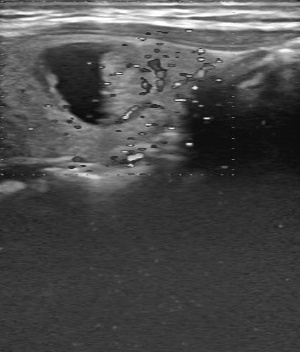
Thyroid ultrasound.
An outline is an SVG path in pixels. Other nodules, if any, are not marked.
nodule: M35 53L31 69L35 90L66 123L81 130L106 132L129 124L144 111L158 89L159 74L154 59L133 41L67 40L47 43Z
biopsy: benign